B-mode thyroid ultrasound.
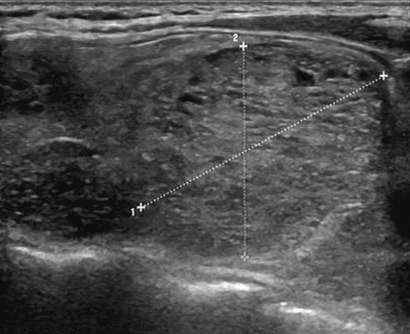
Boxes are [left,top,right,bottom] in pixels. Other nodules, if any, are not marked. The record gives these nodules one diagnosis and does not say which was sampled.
Finding: Two nodules are marked, from left to right: [0,138,130,244]; [134,41,399,256].
Diagnosis on record: benign, recorded for the image as a whole.